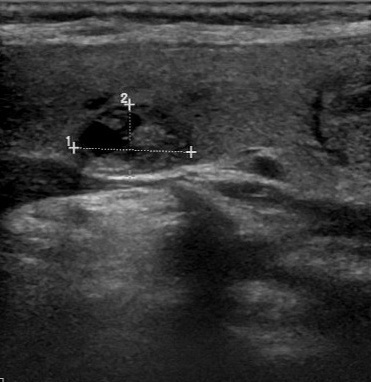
Neck ultrasound showing the thyroid, grey scale.
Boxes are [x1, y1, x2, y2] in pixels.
Benign nodule (needle biopsy): [74, 99, 203, 177].